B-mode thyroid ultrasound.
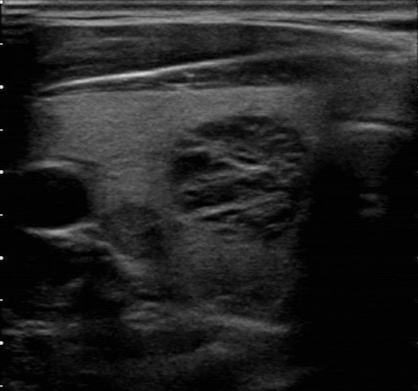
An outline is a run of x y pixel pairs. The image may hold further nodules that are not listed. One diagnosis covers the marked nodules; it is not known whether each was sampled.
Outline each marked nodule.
There are two marked nodules (left to right): 99 214 98 227 102 239 111 250 121 255 136 258 165 259 174 253 178 246 179 238 168 215 158 207 141 201 107 209; 284 118 239 111 195 121 178 132 163 161 166 199 178 219 194 232 229 249 255 248 282 239 302 210 313 175 313 159 305 138.
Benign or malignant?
One diagnosis is recorded for this image: benign.